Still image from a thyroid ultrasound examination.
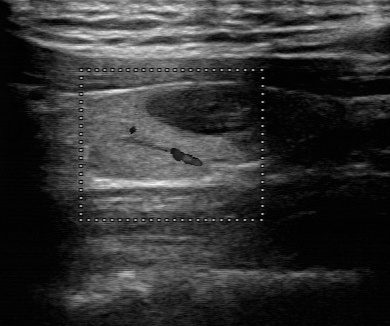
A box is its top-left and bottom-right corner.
Biopsy-proven benign nodule at (144, 84), (259, 140).